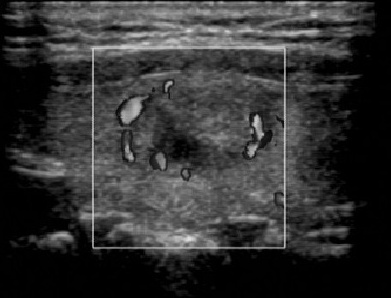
Thyroid ultrasound.
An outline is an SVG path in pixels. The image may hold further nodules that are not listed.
The nodule is at M116 110L119 153L127 163L153 175L195 176L225 171L257 157L268 146L273 126L269 94L260 85L245 80H150L133 87Z. Benign on needle biopsy.